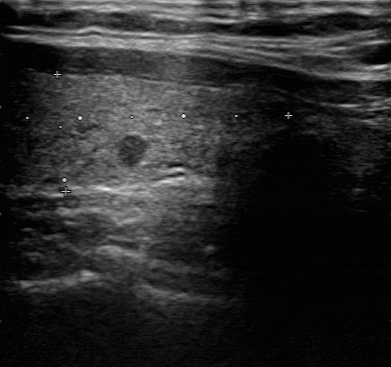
Still image from a thyroid ultrasound examination.
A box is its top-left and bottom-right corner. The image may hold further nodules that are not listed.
The nodule is at (112, 131), (150, 166). It spans about a tenth of the image width.